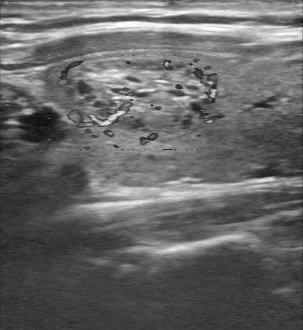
Ultrasound image of the thyroid gland.
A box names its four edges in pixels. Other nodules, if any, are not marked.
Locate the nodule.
left=42, top=48, right=303, bottom=156
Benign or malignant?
Benign.